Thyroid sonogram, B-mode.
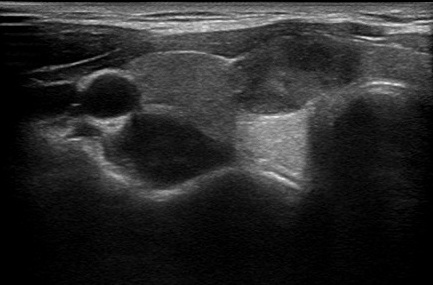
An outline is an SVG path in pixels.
The nodule is at M362 50L353 42L318 34L279 41L234 64L227 84L228 98L239 111L253 115L281 116L301 110L323 95L349 86L358 78L362 68Z. It spans about a third of the image width. Biopsy result: malignant.